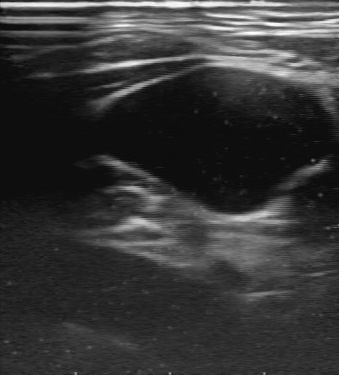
B-mode ultrasound of the thyroid.
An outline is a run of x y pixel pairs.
A nodule is marked at 99 106 97 137 112 162 147 173 207 209 248 219 266 208 299 172 324 164 339 128 315 88 224 63 162 75 120 91. Cytology from needle biopsy was benign.